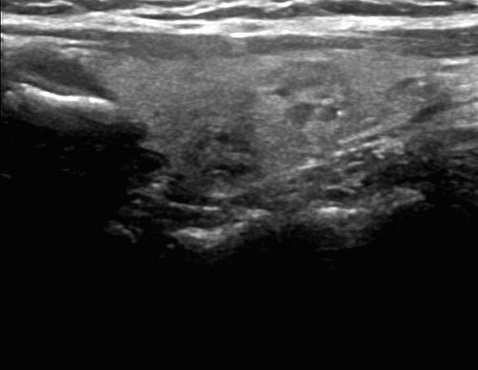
Neck ultrasound showing the thyroid, grey scale.
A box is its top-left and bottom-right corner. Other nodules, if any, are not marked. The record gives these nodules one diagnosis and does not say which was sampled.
There are three marked nodules (left to right): (179, 128), (261, 192); (247, 60), (353, 144); (383, 75), (441, 107). One diagnosis is recorded for this image: benign.